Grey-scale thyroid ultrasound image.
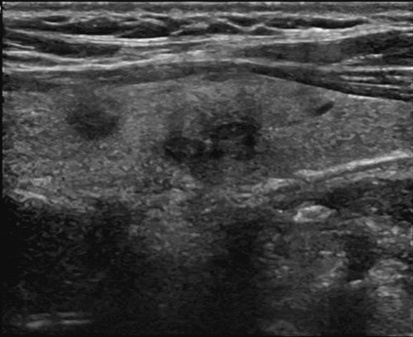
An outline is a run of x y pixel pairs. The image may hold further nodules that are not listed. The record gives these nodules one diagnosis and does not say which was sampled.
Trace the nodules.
Two nodules are marked, from left to right: 90 91 69 102 64 110 64 115 68 124 82 141 86 143 99 143 112 135 123 115 117 101 99 92; 151 149 159 159 204 188 228 187 240 191 267 181 271 173 265 106 250 93 189 93 181 97 167 118 164 137.
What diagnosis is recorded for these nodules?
The diagnosis recorded for this image is malignant.